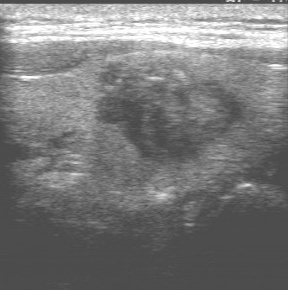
Neck ultrasound showing the thyroid, grey scale.
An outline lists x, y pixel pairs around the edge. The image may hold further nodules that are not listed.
{"nodules": [{"outline": [96, 73, 94, 86, 101, 98, 97, 105, 99, 124, 111, 131, 117, 127, 124, 141, 141, 154, 178, 163, 197, 161, 201, 145, 236, 122, 241, 111, 217, 79, 198, 79, 186, 64, 176, 59, 136, 63, 113, 58]}], "biopsy": "malignant"}